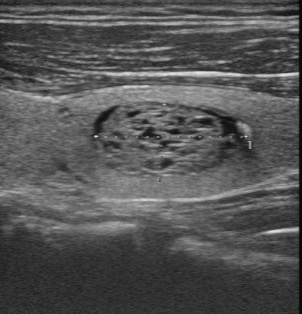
Neck ultrasound showing the thyroid, grey scale.
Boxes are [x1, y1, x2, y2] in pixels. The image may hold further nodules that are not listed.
Benign nodule (needle biopsy): [91, 102, 247, 176].